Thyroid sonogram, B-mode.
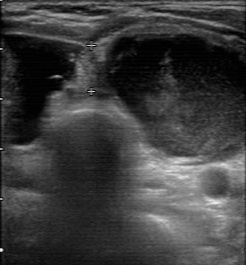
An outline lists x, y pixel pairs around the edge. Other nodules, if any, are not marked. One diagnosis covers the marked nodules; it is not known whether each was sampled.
{"nodules": [{"outline": [82, 44, 32, 31, 5, 34, 2, 45, 5, 145, 25, 146, 35, 143, 41, 133, 47, 102, 54, 92, 63, 88, 72, 78]}, {"outline": [113, 42, 103, 62, 105, 87, 141, 137, 157, 151, 171, 156, 208, 156, 232, 150, 243, 139, 244, 75, 236, 52, 204, 38, 123, 36]}], "recorded_diagnosis": "benign"}